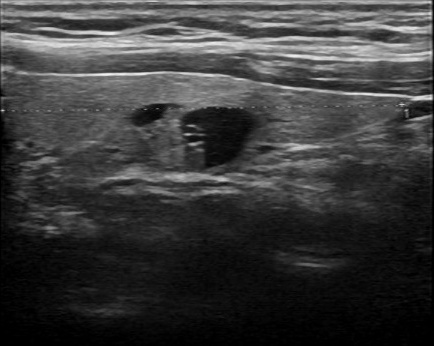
B-mode ultrasound of the thyroid.
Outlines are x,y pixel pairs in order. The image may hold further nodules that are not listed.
Nodule: [130,116,131,131,147,156,166,170,191,173,218,168,238,160,252,140,255,124,245,110,222,105,204,108,175,104,137,105]
Biopsy result: benign